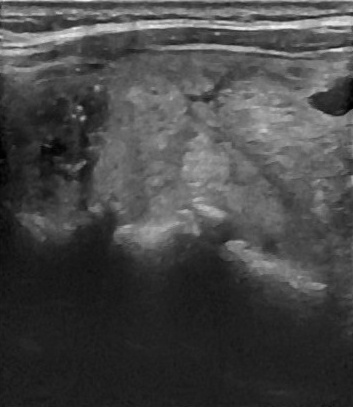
B-mode ultrasound of the thyroid.
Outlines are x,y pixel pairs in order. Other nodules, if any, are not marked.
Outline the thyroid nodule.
[110,74,98,70,23,80,9,90,2,137,2,192,10,206,39,215,84,213,91,194,94,163,109,127]
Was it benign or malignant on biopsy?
Malignant.